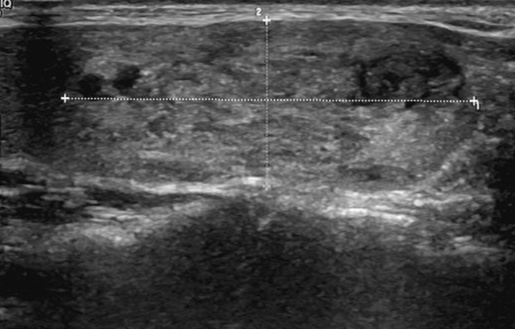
B-mode ultrasound of the thyroid.
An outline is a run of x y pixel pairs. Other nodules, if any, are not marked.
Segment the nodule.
483 112 470 64 453 39 374 17 264 18 82 59 55 105 74 142 123 153 129 173 149 181 250 176 311 191 411 187 462 151
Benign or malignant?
Benign on needle biopsy.